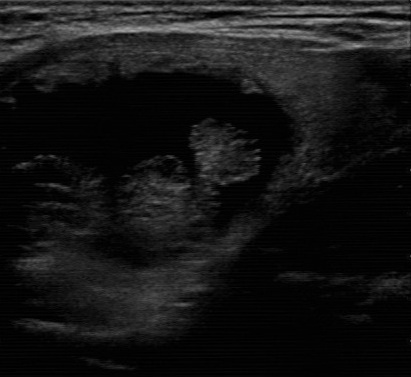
B-mode ultrasound of the thyroid.
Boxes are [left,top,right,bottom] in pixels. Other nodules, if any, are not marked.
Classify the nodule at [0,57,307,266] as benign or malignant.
Benign.